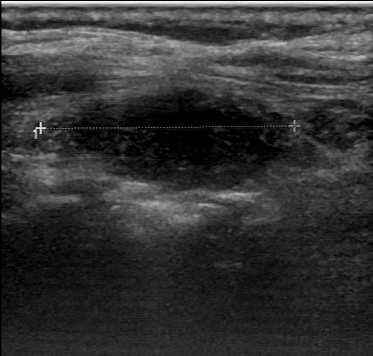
B-mode thyroid ultrasound.
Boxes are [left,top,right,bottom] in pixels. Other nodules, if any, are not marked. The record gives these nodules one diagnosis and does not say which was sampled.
Findings: There are two marked nodules (left to right): [41,88,289,195]; [307,104,373,152].
Recorded diagnosis: benign, recorded for the image as a whole.